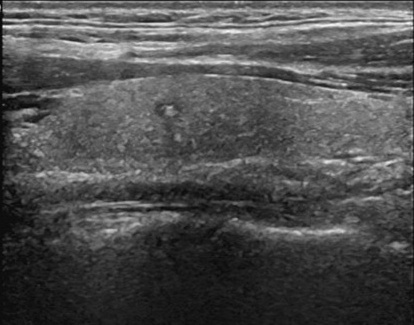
Still image from a thyroid ultrasound examination.
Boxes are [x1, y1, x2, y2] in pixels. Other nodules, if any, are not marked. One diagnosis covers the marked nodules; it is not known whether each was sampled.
Ultrasound: Two nodules are marked, from left to right: [158, 103, 183, 122]; [170, 129, 185, 143].
Diagnosis: benign, recorded for the image as a whole.